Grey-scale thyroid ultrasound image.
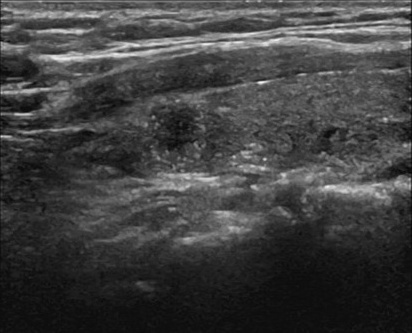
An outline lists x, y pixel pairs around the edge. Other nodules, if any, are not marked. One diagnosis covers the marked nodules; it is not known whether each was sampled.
{"nodules": [{"outline": [197, 101, 185, 98, 173, 99, 157, 104, 150, 110, 147, 119, 148, 140, 153, 151, 168, 165, 179, 166, 190, 163, 201, 158, 210, 138, 208, 108]}, {"outline": [255, 134, 255, 142, 260, 147, 275, 154, 298, 157, 353, 156, 379, 149, 384, 142, 383, 136, 375, 129, 344, 120, 279, 122, 263, 126]}], "recorded_diagnosis": "malignant"}